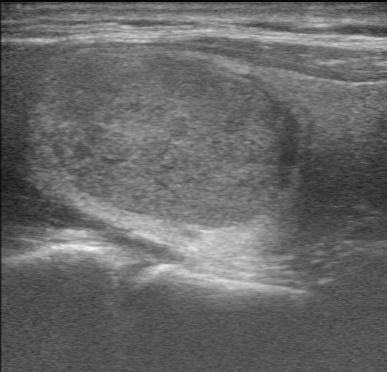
Grey-scale thyroid ultrasound image.
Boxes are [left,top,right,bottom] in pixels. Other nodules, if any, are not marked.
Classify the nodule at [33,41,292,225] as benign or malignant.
Cytology from needle biopsy was benign.